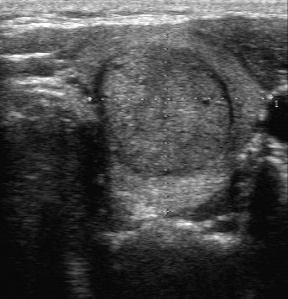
B-mode ultrasound of the thyroid.
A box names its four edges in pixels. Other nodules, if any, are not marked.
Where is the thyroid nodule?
left=84, top=32, right=242, bottom=184
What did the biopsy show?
It was benign on biopsy.